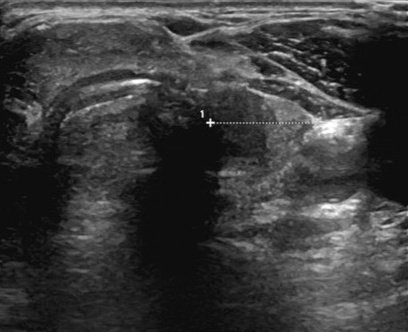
Still image from a thyroid ultrasound examination.
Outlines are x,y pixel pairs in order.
nodule: [207,109,207,123,216,136,232,148,262,159,279,159,290,156,307,145,316,128,309,115,296,103,248,85,236,85,216,96]
biopsy: benign